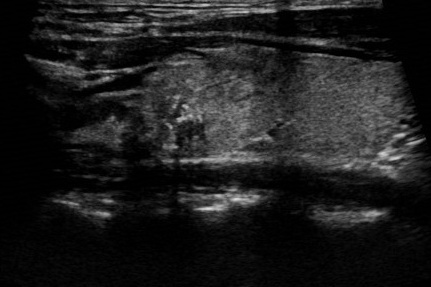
B-mode ultrasound of the thyroid.
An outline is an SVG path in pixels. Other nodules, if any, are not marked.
A focal thyroid nodule is seen at M181 104L177 106L169 120L168 127L172 135L177 139L191 144L202 141L209 133V120L206 113L197 105L190 103Z. Biopsy result: malignant.